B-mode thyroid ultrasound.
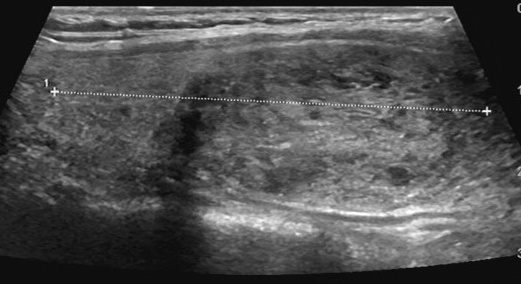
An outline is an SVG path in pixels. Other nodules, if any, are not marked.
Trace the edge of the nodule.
M457 115L443 74L406 48L285 46L245 54L187 85L163 118L159 141L165 165L194 186L378 213L419 200L446 178L457 158Z
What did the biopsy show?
Benign.